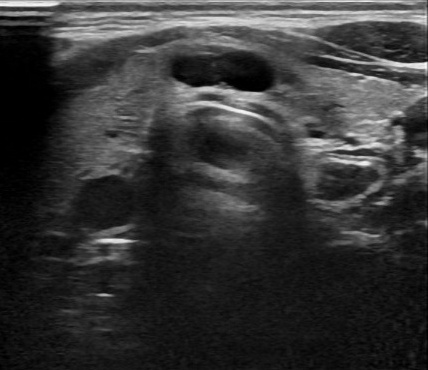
B-mode ultrasound of the thyroid.
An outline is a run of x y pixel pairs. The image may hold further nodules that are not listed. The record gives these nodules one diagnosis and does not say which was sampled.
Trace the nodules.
Three nodules are marked, from left to right: 136 194 128 183 118 176 100 176 89 180 74 195 69 213 75 223 85 228 93 230 121 229 131 224 136 212; 274 72 269 62 251 51 231 50 217 57 196 55 180 57 171 62 170 79 181 86 212 86 236 90 269 91 274 83; 313 174 313 189 319 198 333 201 350 201 364 195 375 176 373 166 361 162 331 162 320 165.
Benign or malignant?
The diagnosis recorded for this image is benign.